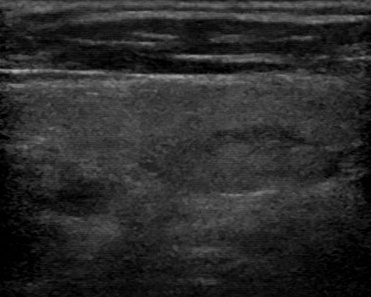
B-mode thyroid ultrasound.
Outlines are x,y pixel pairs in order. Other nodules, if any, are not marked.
A thyroid nodule, benign on biopsy, at [145,165,148,172,163,179,244,195,325,180,343,169,344,161,326,146,276,129,231,126,201,133,150,157].